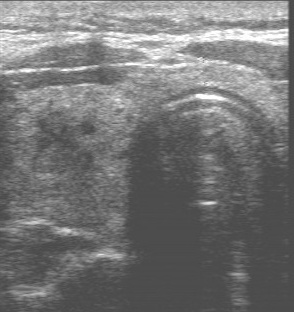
Grey-scale thyroid ultrasound image.
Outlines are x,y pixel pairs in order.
Location: [49,112,36,124,31,143,30,164,37,173,47,176,73,176,85,172,91,167,91,133,86,116,70,111]
Cytology: benign